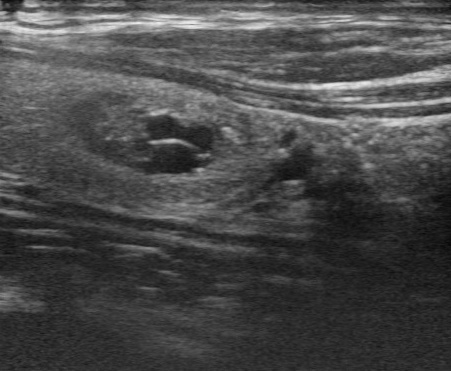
B-mode ultrasound of the thyroid.
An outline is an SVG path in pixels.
Location: M66 111L71 141L81 153L101 164L160 178L204 177L218 165L219 143L215 132L197 119L161 101L109 87L82 96Z
Cytology: benign